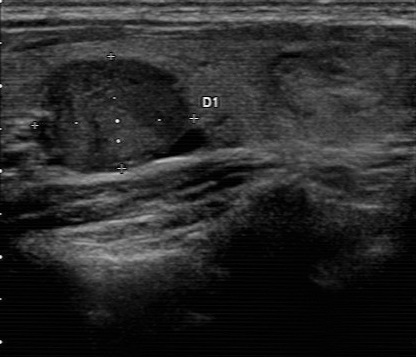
Still image from a thyroid ultrasound examination.
Calipers are visible.
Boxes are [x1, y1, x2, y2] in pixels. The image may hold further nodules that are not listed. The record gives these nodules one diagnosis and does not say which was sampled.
Two nodules are marked, from left to right: [28, 57, 198, 174]; [260, 45, 387, 128]. One diagnosis is recorded for this image: benign.